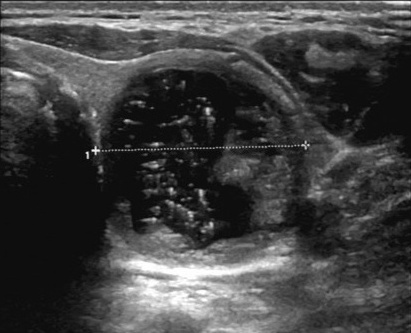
B-mode thyroid ultrasound.
The image carries calipers.
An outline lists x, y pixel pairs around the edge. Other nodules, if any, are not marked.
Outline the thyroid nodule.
[143, 71, 121, 88, 96, 149, 96, 196, 110, 234, 164, 265, 216, 266, 244, 257, 281, 233, 307, 182, 305, 135, 292, 114, 251, 80, 227, 71, 183, 66]
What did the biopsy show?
Cytology from needle biopsy was benign.